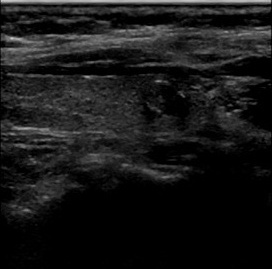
Grey-scale thyroid ultrasound image.
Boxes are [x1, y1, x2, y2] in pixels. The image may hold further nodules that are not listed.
{"nodules": [{"box": [132, 71, 195, 131]}], "biopsy": "malignant"}